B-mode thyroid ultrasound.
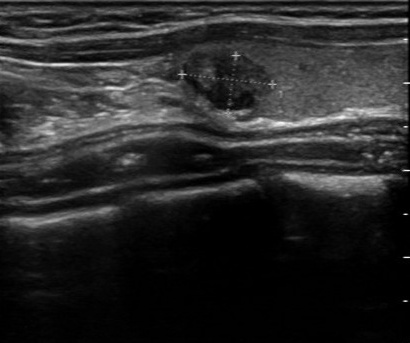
Calipers are visible.
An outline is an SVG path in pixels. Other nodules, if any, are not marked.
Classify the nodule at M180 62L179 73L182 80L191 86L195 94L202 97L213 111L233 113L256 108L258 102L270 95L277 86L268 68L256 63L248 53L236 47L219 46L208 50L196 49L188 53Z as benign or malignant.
Malignant.